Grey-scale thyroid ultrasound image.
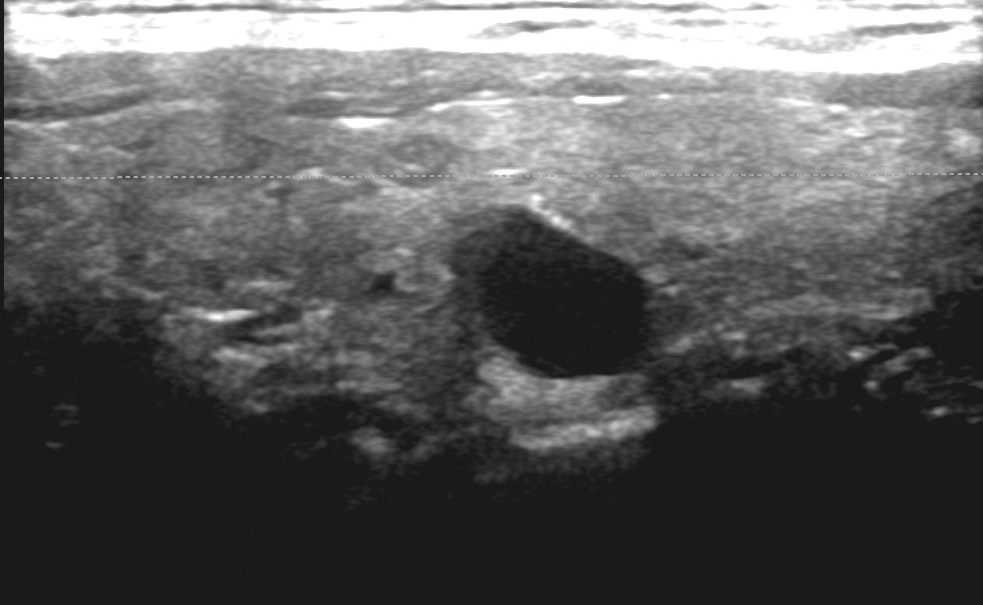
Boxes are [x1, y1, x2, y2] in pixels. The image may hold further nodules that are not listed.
{"nodules": [{"box": [452, 198, 661, 381]}], "biopsy": "benign"}